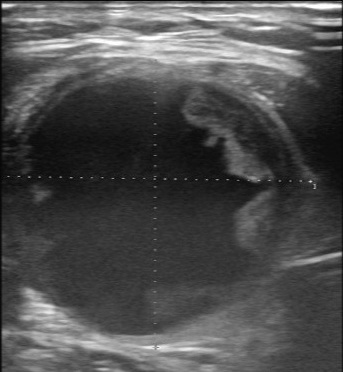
Neck ultrasound showing the thyroid, grey scale.
Calipers are visible.
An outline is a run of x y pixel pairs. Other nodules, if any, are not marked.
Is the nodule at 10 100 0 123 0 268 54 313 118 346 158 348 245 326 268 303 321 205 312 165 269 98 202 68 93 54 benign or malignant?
Benign.